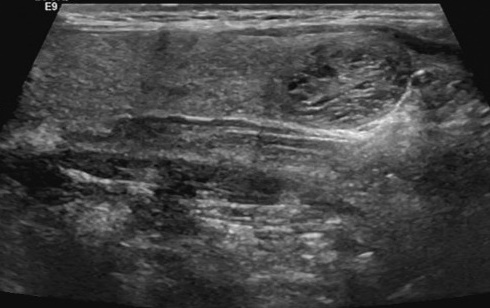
B-mode ultrasound of the thyroid.
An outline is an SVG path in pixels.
Nodule: M417 60L407 45L389 36L345 40L301 53L278 67L263 91V103L270 112L309 126L348 130L374 126L386 121L402 100Z
Biopsy result: benign